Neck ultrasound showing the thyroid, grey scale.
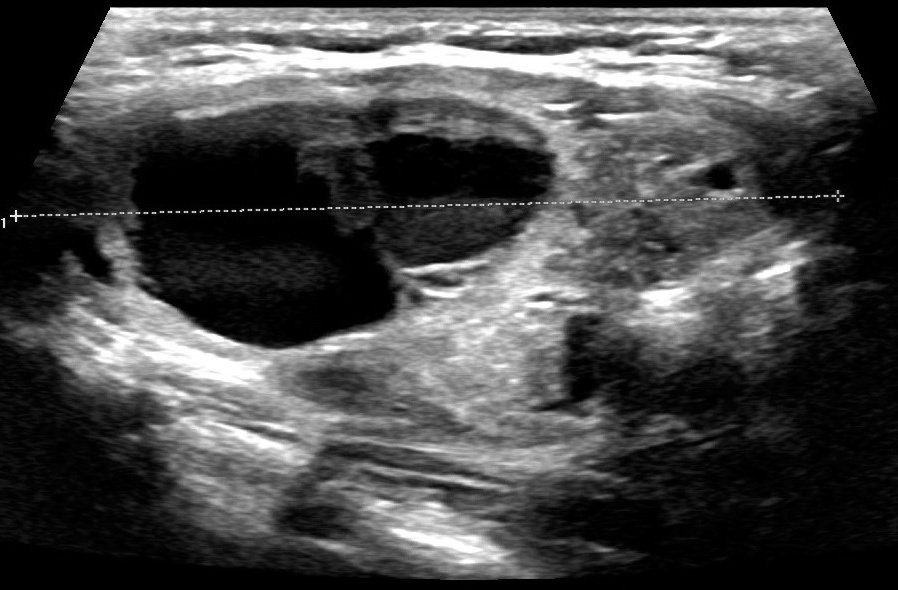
Calipers are visible.
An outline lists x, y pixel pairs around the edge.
Benign nodule (needle biopsy): [554, 135, 520, 110, 455, 92, 251, 101, 175, 119, 125, 171, 136, 214, 133, 290, 214, 336, 276, 352, 438, 310, 468, 293, 545, 207, 558, 180]. It spans about half of the image width.